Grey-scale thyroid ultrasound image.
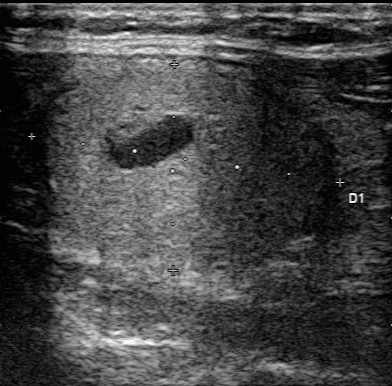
Calipers are visible.
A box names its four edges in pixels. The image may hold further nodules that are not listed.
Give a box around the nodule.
left=101, top=104, right=194, bottom=173
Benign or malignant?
Cytology from needle biopsy was benign.